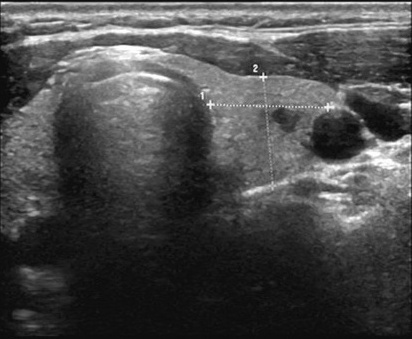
Thyroid sonogram, B-mode.
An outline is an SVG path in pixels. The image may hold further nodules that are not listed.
Ultrasound: A focal thyroid nodule is seen at M263 106L261 110V120L267 127L275 131L292 132L299 128L302 119L299 110L291 103L280 101Z. It spans about a tenth of the image width.
Diagnosis: malignant.